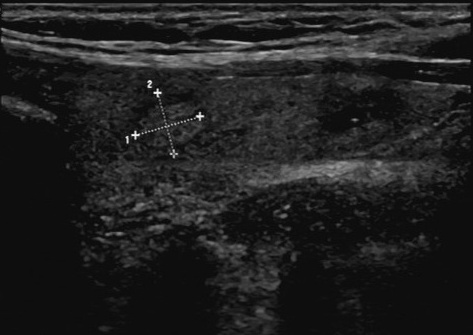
Neck ultrasound showing the thyroid, grey scale.
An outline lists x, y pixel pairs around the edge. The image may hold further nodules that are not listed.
{"nodules": [{"outline": [149, 94, 135, 106, 126, 128, 126, 139, 138, 157, 152, 163, 175, 163, 191, 154, 203, 143, 206, 122, 202, 106, 176, 91, 160, 91]}], "biopsy": "benign"}